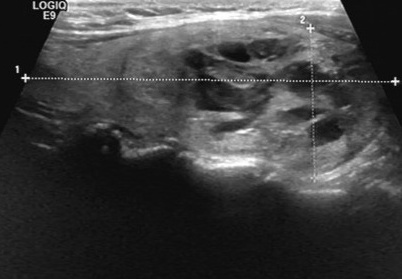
B-mode thyroid ultrasound.
Calipers have been placed.
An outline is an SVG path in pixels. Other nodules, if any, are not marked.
The nodule is at M378 85L357 46L312 24L202 28L162 37L128 52L119 77L121 99L145 130L307 176L328 175L357 155L378 117Z. Benign on needle biopsy.